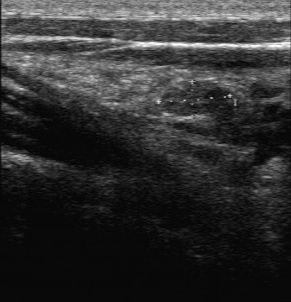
Neck ultrasound showing the thyroid, grey scale.
Calipers have been placed.
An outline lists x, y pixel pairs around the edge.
A thyroid nodule, malignant on biopsy, at [158, 99, 158, 108, 167, 115, 177, 119, 193, 116, 229, 118, 233, 116, 235, 112, 235, 97, 226, 87, 216, 82, 192, 76, 181, 77, 166, 85, 160, 93].